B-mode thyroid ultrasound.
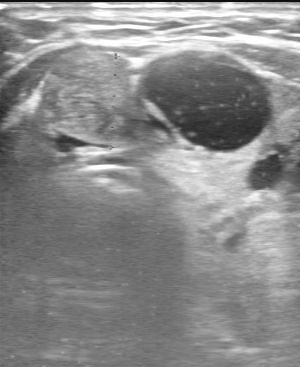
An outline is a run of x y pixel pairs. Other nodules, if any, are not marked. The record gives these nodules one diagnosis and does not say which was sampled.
A lobed area that may be several touching nodules is marked at 270 87 265 76 240 58 213 48 176 48 143 63 106 51 72 49 45 63 35 121 41 135 52 139 64 135 123 149 186 139 208 150 230 152 259 140 271 122. One diagnosis is recorded for this image: benign.